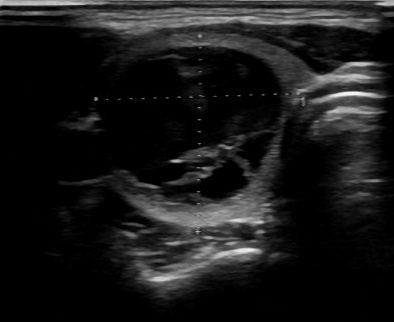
B-mode ultrasound of the thyroid.
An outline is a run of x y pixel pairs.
nodule: 274 62 209 41 179 39 126 46 110 61 83 108 97 161 147 221 208 211 246 196 276 148 291 103
biopsy: benign